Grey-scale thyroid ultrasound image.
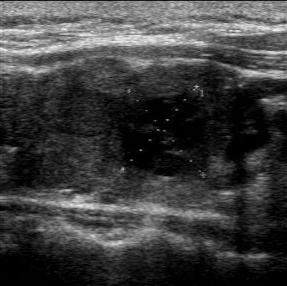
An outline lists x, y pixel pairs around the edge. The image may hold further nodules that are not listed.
{"nodules": [{"outline": [0, 75, 0, 174, 20, 192, 81, 204, 202, 212, 235, 201, 263, 175, 269, 142, 260, 102, 245, 76, 226, 64, 105, 54]}], "biopsy": "benign"}